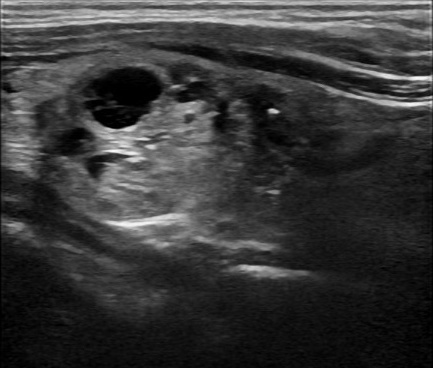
Neck ultrasound showing the thyroid, grey scale.
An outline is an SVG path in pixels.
Findings: A focal thyroid nodule is seen at M30 113L33 151L46 176L82 206L120 218L185 215L249 199L291 174L304 155L303 120L285 93L205 61L152 60L88 70L40 97Z.
Cytology: benign.